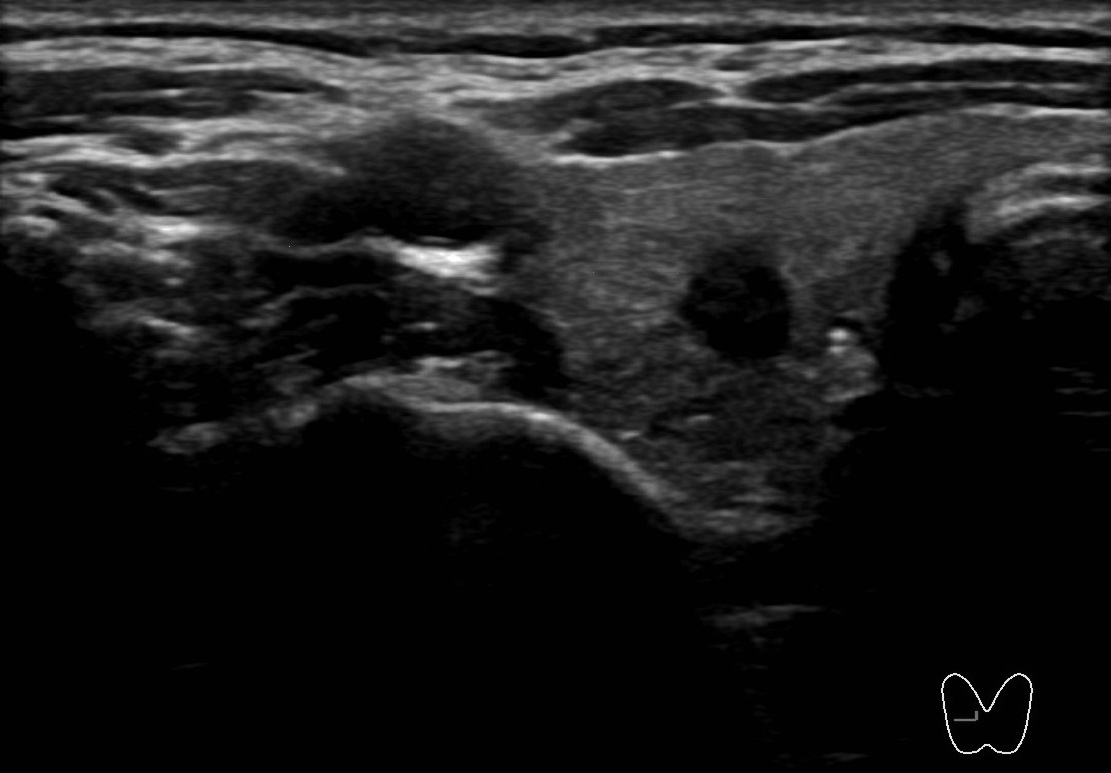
Grey-scale thyroid ultrasound image.
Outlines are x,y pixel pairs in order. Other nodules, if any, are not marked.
Thyroid nodule: [724,229,704,239,689,259,677,307,695,335,712,350,739,361,771,361,788,346,794,322,794,290,784,269,784,251,762,229]. Biopsy result: malignant.